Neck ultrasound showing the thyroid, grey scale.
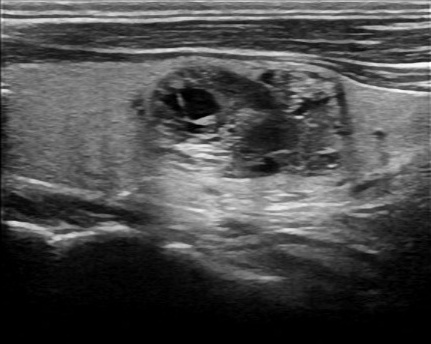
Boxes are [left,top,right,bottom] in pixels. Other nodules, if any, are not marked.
The nodule is at [134,69,344,178]. Its width is about half of the image's. Needle biopsy: benign.